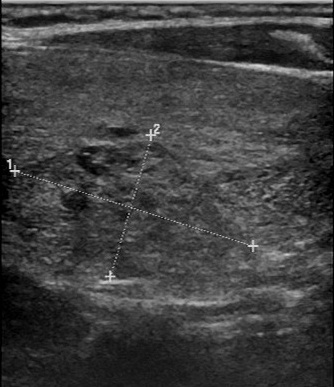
B-mode thyroid ultrasound.
Calipers have been placed.
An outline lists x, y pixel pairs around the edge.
Finding: There is a thyroid nodule at [3, 171, 5, 228, 23, 261, 46, 275, 192, 282, 246, 274, 257, 267, 242, 219, 215, 181, 141, 126, 92, 124, 57, 151, 11, 163]. It spans about three quarters of the image width.
Biopsy outcome: benign.